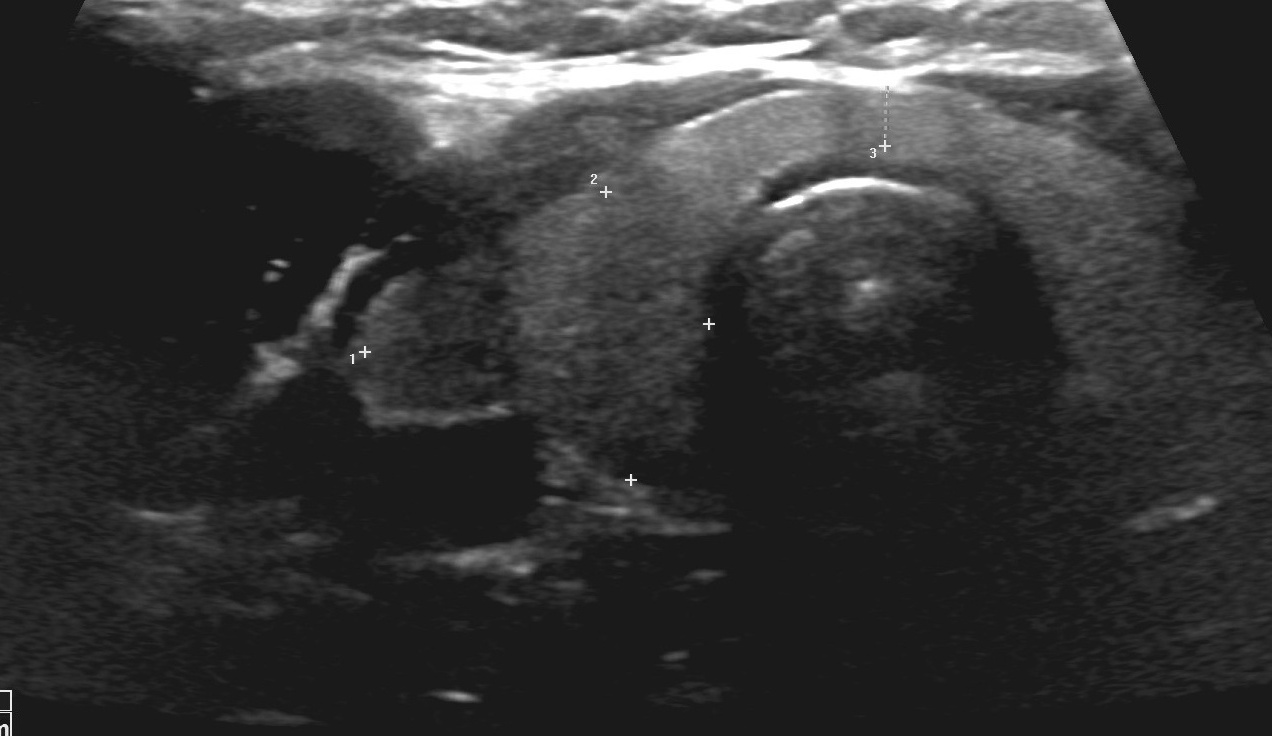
B-mode ultrasound of the thyroid.
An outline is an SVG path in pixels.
Benign nodule (needle biopsy): M503 274L467 259L429 274L403 295L377 355L390 395L421 410L505 399L512 384L518 348V300Z. It spans about a tenth of the image width.